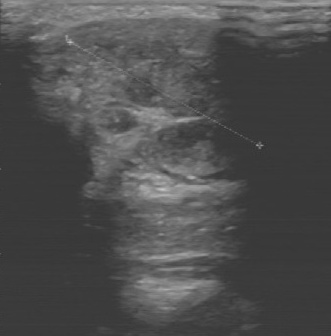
Neck ultrasound showing the thyroid, grey scale.
Calipers are visible.
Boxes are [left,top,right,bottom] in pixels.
The nodule is at [124,60,214,112]. Its width is about a quarter of the image's. It was malignant on biopsy.